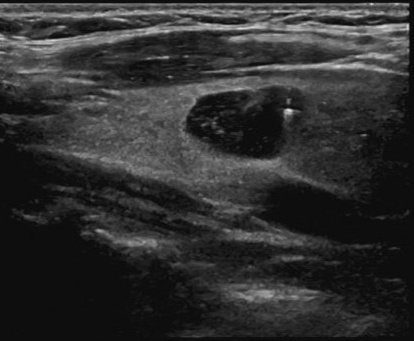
B-mode thyroid ultrasound.
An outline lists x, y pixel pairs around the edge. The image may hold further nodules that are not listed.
{"nodules": [{"outline": [306, 92, 297, 85, 271, 84, 255, 90, 233, 88, 199, 94, 183, 116, 182, 132, 212, 152, 247, 163, 266, 163, 277, 158, 292, 145, 308, 109]}], "biopsy": "benign"}